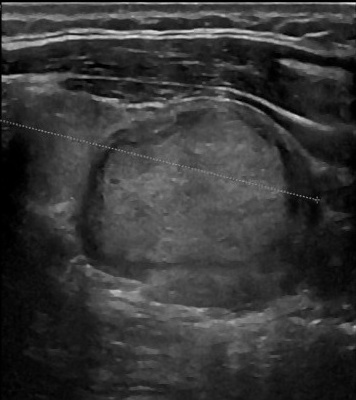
Grey-scale thyroid ultrasound image.
Calipers are visible.
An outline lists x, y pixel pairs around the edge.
Biopsy-proven benign nodule at [120, 125, 95, 155, 79, 208, 78, 239, 100, 272, 179, 307, 258, 308, 293, 294, 311, 264, 322, 214, 312, 169, 281, 128, 242, 102, 220, 99, 166, 103].